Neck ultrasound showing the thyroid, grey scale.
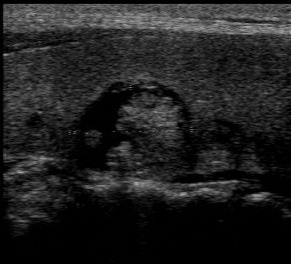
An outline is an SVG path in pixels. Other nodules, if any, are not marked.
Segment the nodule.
M72 122L69 135L72 157L95 169L123 175H182L195 168L201 154L187 101L180 92L151 81L124 79L106 86Z
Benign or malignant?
Benign.